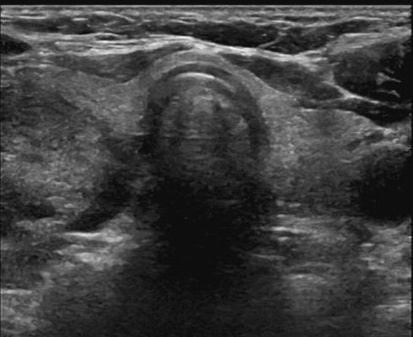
B-mode ultrasound of the thyroid.
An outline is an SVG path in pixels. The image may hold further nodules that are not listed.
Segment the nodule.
M1 86L0 185L10 211L34 232L72 229L102 216L118 196L126 162L124 148L107 131L96 112L31 83Z
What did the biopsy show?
Needle biopsy: benign.